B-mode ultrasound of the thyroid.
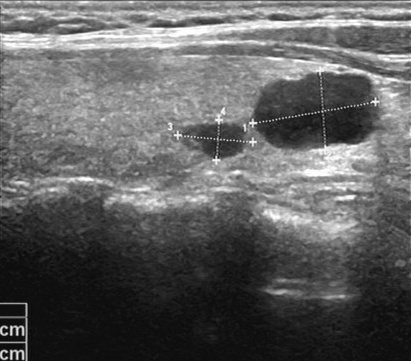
Calipers are visible.
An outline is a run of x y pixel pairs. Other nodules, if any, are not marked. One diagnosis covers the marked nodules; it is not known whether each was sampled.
There are two marked nodules (left to right): 180 126 178 137 182 146 205 158 224 160 234 157 242 152 247 144 247 133 244 125 229 121 210 120 194 122; 375 79 369 74 345 69 315 71 292 80 267 78 251 93 249 118 262 138 285 153 311 152 337 144 361 144 373 133 378 123 379 89. One diagnosis is recorded for this image: benign.